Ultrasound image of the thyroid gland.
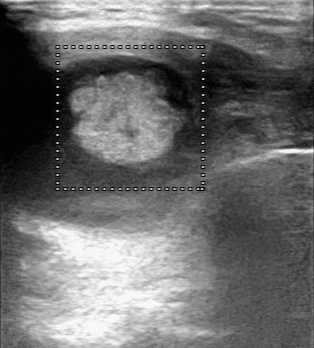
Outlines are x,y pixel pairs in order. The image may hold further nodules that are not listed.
Thyroid nodule: [61,68,51,98,53,129,69,162,83,176,134,189,161,187,179,178,193,148,201,112,199,96,191,81,169,66,134,54,80,55]. Needle biopsy: benign.